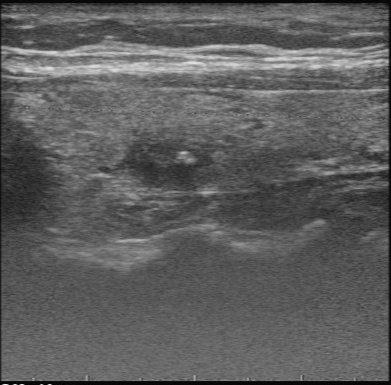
Thyroid sonogram, B-mode.
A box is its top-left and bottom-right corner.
Benign nodule (needle biopsy): (124, 142), (211, 190). Its width is about a fifth of the image's.